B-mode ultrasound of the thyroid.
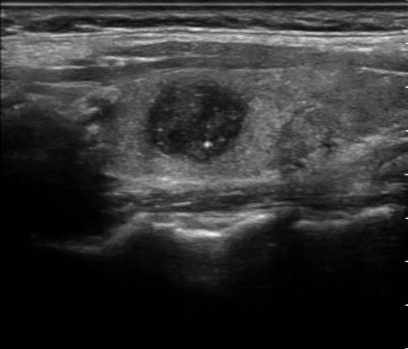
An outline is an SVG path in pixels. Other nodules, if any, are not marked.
A thyroid nodule, malignant on biopsy, at M172 74L157 83V93L143 106L141 131L147 145L158 156L174 157L190 165L208 169L220 163L232 151L249 120L251 100L230 83L198 74Z.